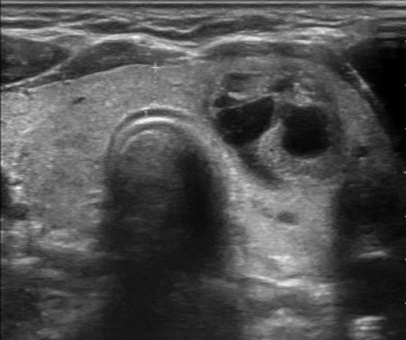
Still image from a thyroid ultrasound examination.
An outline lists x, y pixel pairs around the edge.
Findings: A focal thyroid nodule is seen at [207, 74, 199, 92, 198, 112, 215, 132, 245, 181, 267, 190, 295, 192, 337, 183, 348, 174, 351, 143, 342, 98, 328, 68, 303, 61, 248, 56].
Cytology: benign.